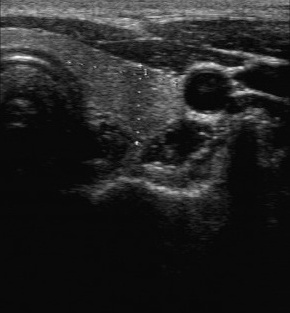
B-mode thyroid ultrasound.
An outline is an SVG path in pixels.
The nodule is at M119 66L116 74V98L119 105L129 115L137 117H147L158 99L159 68L146 62H132Z. Needle biopsy: malignant.